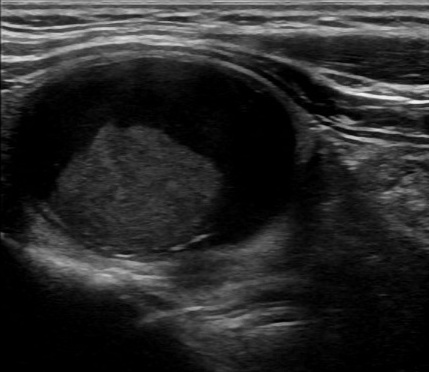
B-mode ultrasound of the thyroid.
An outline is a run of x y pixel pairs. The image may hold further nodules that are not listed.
Finding: A focal thyroid nodule is seen at 14 116 7 160 11 188 59 232 102 253 194 253 256 240 273 226 293 187 293 121 285 104 256 78 219 63 96 61 35 88. Its width is about two thirds of the image's.
Biopsy outcome: benign.